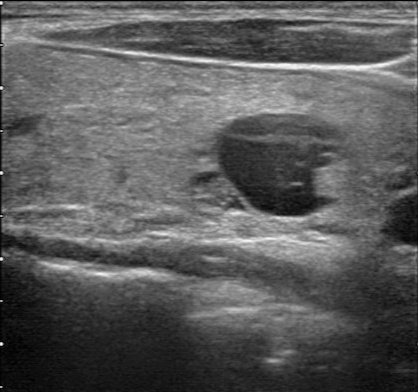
Still image from a thyroid ultrasound examination.
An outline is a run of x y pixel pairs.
Findings: The nodule is at 218 131 215 154 224 176 258 209 278 215 313 215 331 209 342 198 352 171 353 152 349 140 330 120 301 113 255 113 233 119. It spans about a third of the image width.
Cytology: benign.